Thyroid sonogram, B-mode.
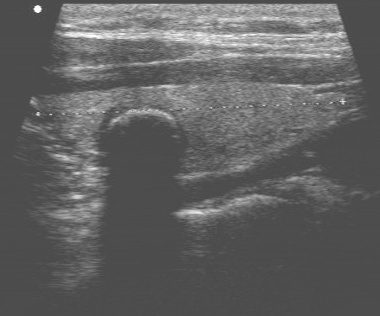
The image carries calipers.
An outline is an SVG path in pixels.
A nodule is marked at M100 127L97 148L103 159L108 162L153 173L181 172L185 167L182 129L175 115L167 108L143 101L122 105L113 110Z. Cytology from needle biopsy was malignant.